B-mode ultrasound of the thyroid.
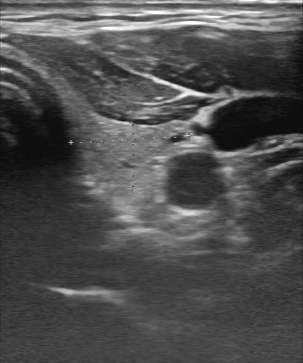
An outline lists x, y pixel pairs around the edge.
Ultrasound: The nodule is at [3, 37, 53, 90, 95, 116, 152, 128, 174, 125, 219, 106, 232, 91, 232, 74, 226, 66, 183, 50, 107, 37, 63, 39, 12, 31].
Biopsy: benign.